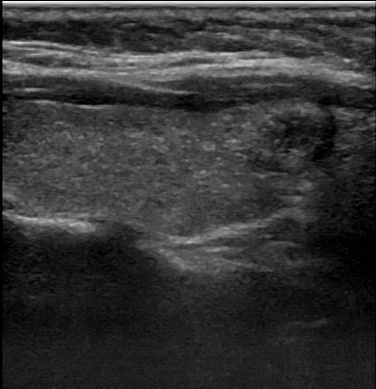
B-mode thyroid ultrasound.
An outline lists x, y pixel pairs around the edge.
Malignant nodule (needle biopsy): [332, 105, 320, 98, 307, 97, 293, 102, 272, 104, 257, 112, 254, 127, 247, 142, 234, 149, 236, 159, 245, 168, 283, 179, 304, 177, 333, 152, 341, 125].